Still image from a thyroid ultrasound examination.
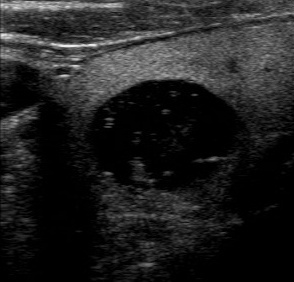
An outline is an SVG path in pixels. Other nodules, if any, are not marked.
nodule: M248 122L238 107L195 78L135 80L107 95L88 116L84 145L96 177L127 194L184 193L226 180L236 173L250 137Z
biopsy: malignant